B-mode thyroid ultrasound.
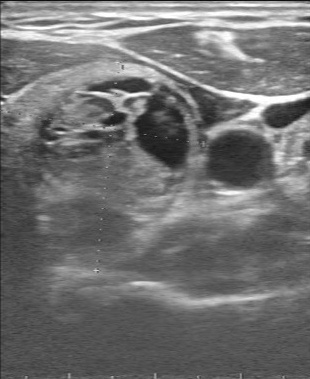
Calipers are visible.
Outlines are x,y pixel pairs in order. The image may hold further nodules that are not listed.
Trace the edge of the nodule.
[101,59,45,73,0,110,0,175,20,243,56,269,93,277,138,261,165,229,184,220,211,149,203,114,176,79,139,64]
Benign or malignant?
It was malignant on biopsy.